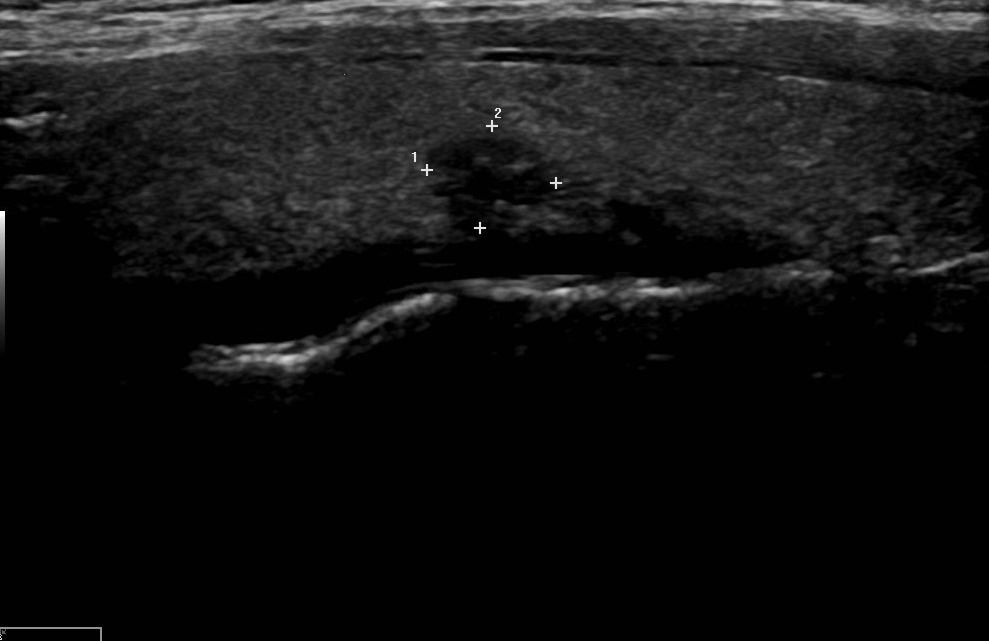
Neck ultrasound showing the thyroid, grey scale.
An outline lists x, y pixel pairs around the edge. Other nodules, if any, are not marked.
{"nodules": [{"outline": [437, 140, 423, 153, 423, 164, 439, 172, 430, 186, 450, 213, 446, 237, 477, 241, 515, 239, 535, 228, 564, 193, 573, 174, 560, 160, 498, 128, 464, 130]}], "biopsy": "malignant"}